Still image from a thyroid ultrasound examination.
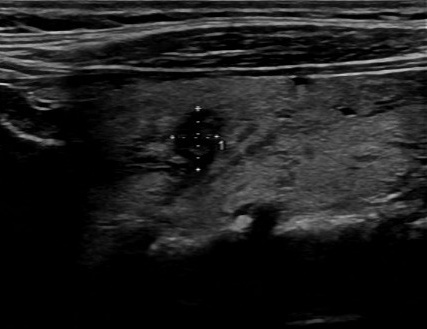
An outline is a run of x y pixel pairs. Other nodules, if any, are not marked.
There is a thyroid nodule at 204 107 190 109 184 113 175 123 172 133 173 155 180 159 186 172 197 179 208 175 224 147 222 118 217 112. It was benign on biopsy.